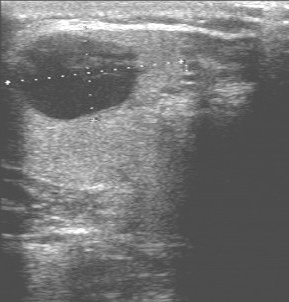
B-mode thyroid ultrasound.
The image carries calipers.
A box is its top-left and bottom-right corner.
There is a thyroid nodule at (17, 32), (132, 118). It spans about two fifths of the image width. It was benign on biopsy.